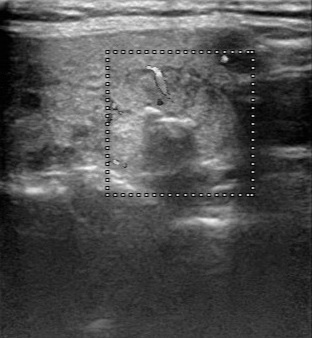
Ultrasound image of the thyroid gland.
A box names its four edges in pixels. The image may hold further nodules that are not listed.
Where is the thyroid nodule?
left=91, top=66, right=257, bottom=213
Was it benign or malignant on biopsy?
Malignant.